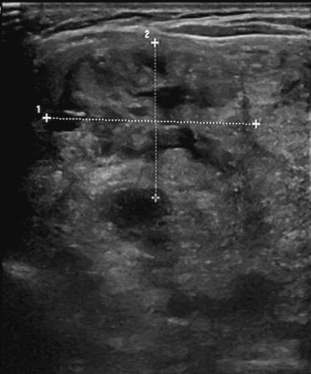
Still image from a thyroid ultrasound examination.
Calipers are visible.
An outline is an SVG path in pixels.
Location: M60 76L47 103V136L71 178L93 189L172 192L208 183L238 163L257 131L255 104L246 82L222 61L184 43L138 41L102 47Z
Cytology: benign